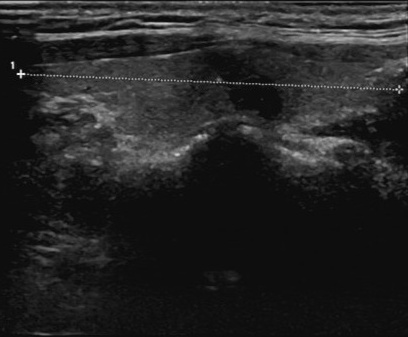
Neck ultrasound showing the thyroid, grey scale.
Calipers are visible.
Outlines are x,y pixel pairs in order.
A nodule is marked at [299,78,281,57,257,47,201,49,173,57,168,103,173,116,233,117,251,125,270,128,290,119,302,108]. Biopsy result: malignant.